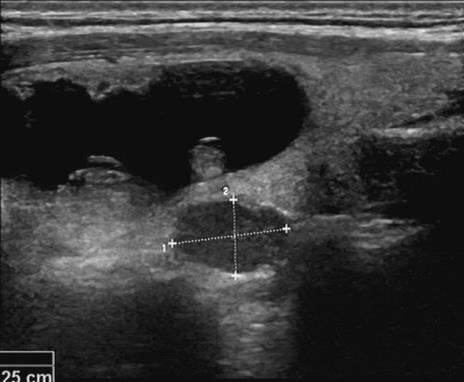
Still image from a thyroid ultrasound examination.
The image carries calipers.
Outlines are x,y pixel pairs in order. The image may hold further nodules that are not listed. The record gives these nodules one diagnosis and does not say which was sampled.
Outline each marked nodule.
One lobed outline is marked, which may hold touching nodules: [314,91,292,61,246,50,28,67,7,79,0,103,0,191,15,208,66,216,191,201,169,233,177,259,215,276,257,274,290,242,279,210,240,196,196,199,291,146,310,123].
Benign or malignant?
One diagnosis is recorded for this image: benign.